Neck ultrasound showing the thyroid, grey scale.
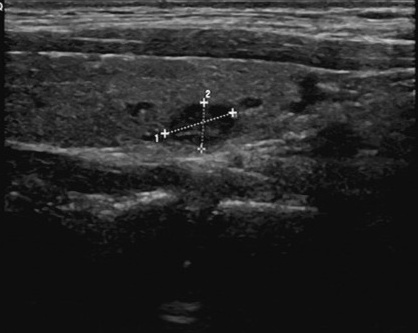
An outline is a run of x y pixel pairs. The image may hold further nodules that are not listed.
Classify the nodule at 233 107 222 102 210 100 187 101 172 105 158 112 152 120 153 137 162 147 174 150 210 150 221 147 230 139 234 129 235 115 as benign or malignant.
Cytology from needle biopsy was benign.